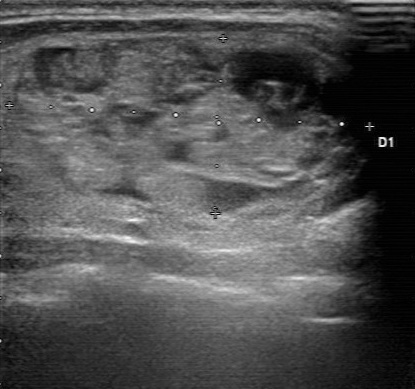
Grey-scale thyroid ultrasound image.
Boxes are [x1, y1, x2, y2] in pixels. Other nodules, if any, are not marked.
{"nodules": [{"box": [8, 28, 356, 215]}], "biopsy": "benign"}